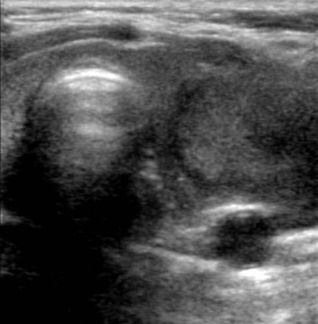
B-mode thyroid ultrasound.
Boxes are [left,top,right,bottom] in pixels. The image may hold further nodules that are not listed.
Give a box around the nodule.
[164,75,318,206]
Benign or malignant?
Cytology from needle biopsy was benign.